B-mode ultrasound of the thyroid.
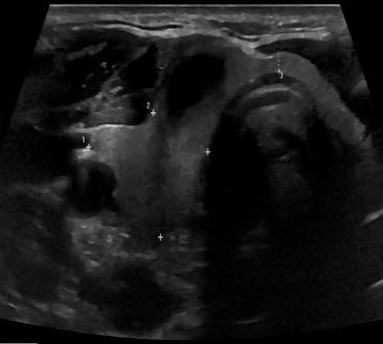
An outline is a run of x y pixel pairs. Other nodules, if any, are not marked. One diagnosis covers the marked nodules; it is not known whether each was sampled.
Two nodules are marked, from left to right: 12 111 15 125 57 137 90 139 139 128 151 118 165 59 162 46 117 31 58 32 35 47; 221 54 212 49 199 50 187 53 170 64 166 72 167 114 182 119 183 113 186 109 206 99 223 79. The diagnosis recorded for this image is benign.